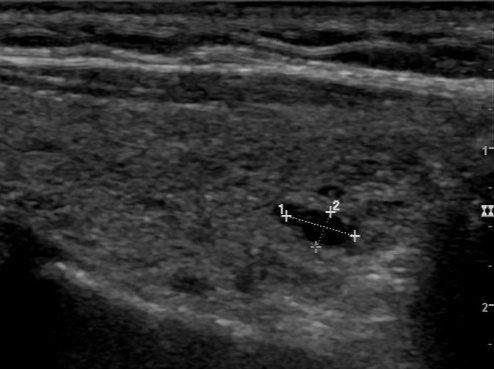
Neck ultrasound showing the thyroid, grey scale.
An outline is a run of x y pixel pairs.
Biopsy-proven benign nodule at 271 204 274 214 285 231 307 245 322 249 343 249 358 240 358 230 353 222 320 206 296 198 279 199. It spans about a sixth of the image width.